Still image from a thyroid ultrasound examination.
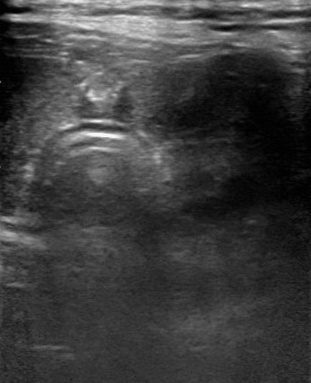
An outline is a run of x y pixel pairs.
Thyroid nodule: 77 80 76 84 86 99 107 107 117 102 127 85 122 75 104 69 95 70. It was benign on biopsy.